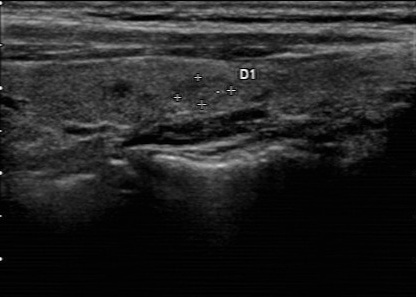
Still image from a thyroid ultrasound examination.
Calipers are visible.
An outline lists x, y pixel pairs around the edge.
Thyroid nodule: [238, 88, 229, 76, 222, 72, 214, 77, 200, 77, 188, 74, 170, 86, 176, 100, 185, 106, 202, 111, 216, 111, 222, 103, 234, 95]. Benign on needle biopsy.